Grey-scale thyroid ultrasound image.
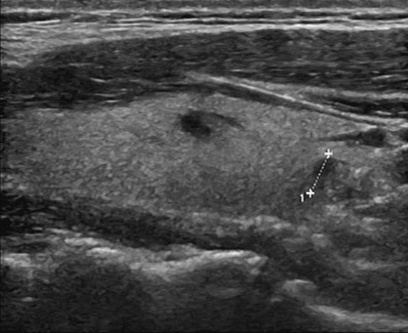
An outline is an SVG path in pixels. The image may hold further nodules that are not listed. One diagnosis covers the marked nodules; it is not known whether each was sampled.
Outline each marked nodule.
Two nodules are marked, from left to right: M180 127L186 137L194 138L199 141H211L226 134L231 130L229 117L210 112H191L181 117Z; M341 159L334 156H321L311 161L301 183V194L305 203H323L337 194L341 185L348 175V166Z.
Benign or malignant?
The diagnosis recorded for this image is benign.